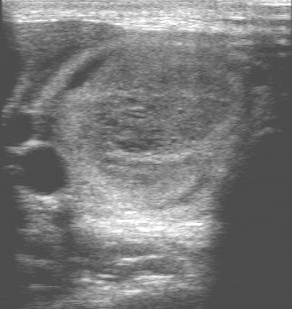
B-mode thyroid ultrasound.
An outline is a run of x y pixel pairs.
nodule: 53 96 53 120 71 148 101 160 142 169 210 156 249 120 252 109 249 77 237 60 201 48 119 46 100 51 75 65
biopsy: benign